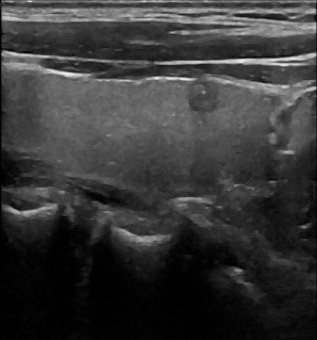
Thyroid sonogram, B-mode.
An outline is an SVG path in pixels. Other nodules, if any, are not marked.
Biopsy-proven benign nodule at M191 79L185 86L183 95V100L189 112L205 115L218 111L220 99V85L207 77H197Z.